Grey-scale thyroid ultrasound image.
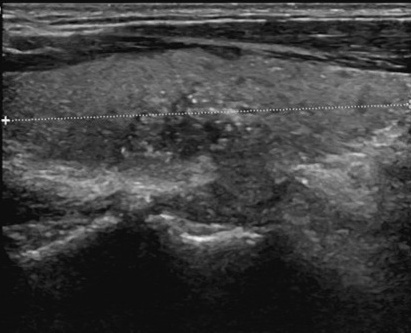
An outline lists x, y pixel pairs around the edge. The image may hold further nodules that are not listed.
{"nodules": [{"outline": [254, 104, 238, 90, 210, 86, 187, 77, 166, 100, 134, 110, 126, 127, 111, 145, 103, 167, 143, 159, 168, 166, 193, 167, 206, 156, 227, 157, 246, 139]}], "biopsy": "malignant"}